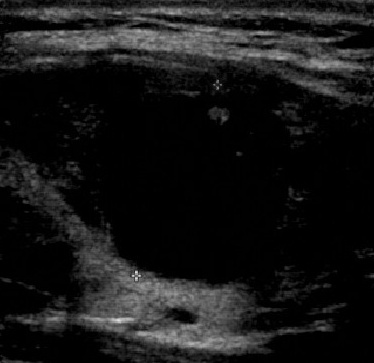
Thyroid sonogram, B-mode.
The image carries calipers.
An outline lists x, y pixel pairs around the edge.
Finding: A focal thyroid nodule is seen at [0, 105, 3, 141, 30, 189, 99, 258, 136, 279, 284, 295, 330, 289, 373, 257, 374, 177, 355, 142, 307, 107, 222, 83, 92, 67, 33, 77].
Biopsy outcome: benign.